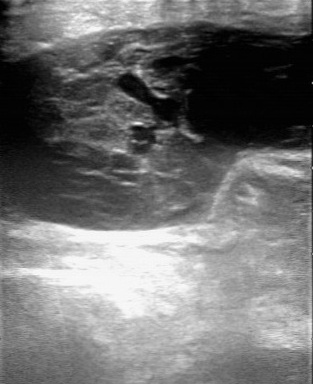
Still image from a thyroid ultrasound examination.
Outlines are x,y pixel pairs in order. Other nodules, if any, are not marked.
The nodule is at [313,39,211,22,140,23,43,39,1,61,0,217,121,232,208,222,245,150,310,148].